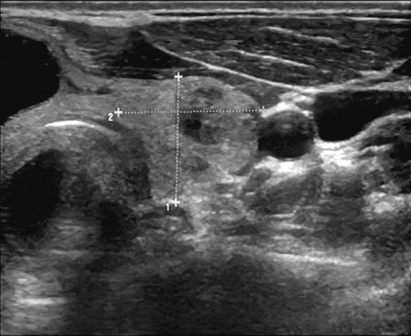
B-mode ultrasound of the thyroid.
Calipers have been placed.
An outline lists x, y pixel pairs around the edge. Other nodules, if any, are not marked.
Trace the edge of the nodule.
[184, 90, 172, 103, 172, 117, 183, 137, 191, 143, 203, 144, 213, 147, 228, 140, 233, 135, 236, 127, 236, 110, 229, 92, 218, 86, 194, 86]
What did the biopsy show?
Needle biopsy: benign.